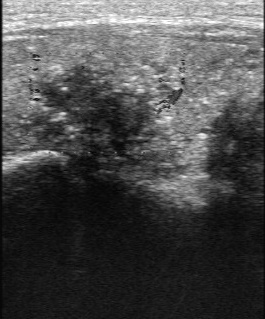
Neck ultrasound showing the thyroid, grey scale.
Calipers are visible.
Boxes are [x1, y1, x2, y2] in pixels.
The nodule is at [6, 35, 194, 180]. Needle biopsy: malignant.